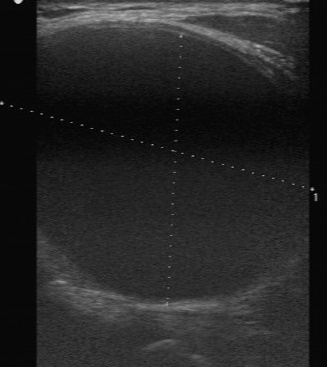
B-mode ultrasound of the thyroid.
The image carries calipers.
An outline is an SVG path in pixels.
Findings: The nodule is at M58 36L46 56L37 131L51 234L70 272L120 298L167 305L219 299L301 263L304 125L286 75L179 23L104 19Z.
Cytology: benign.